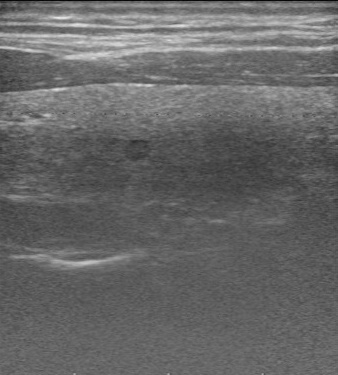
Still image from a thyroid ultrasound examination.
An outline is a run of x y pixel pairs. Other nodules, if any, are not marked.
A small thyroid nodule at 124 141 122 145 122 157 127 161 140 164 149 157 151 150 149 141 143 138 130 138, recorded as malignant.